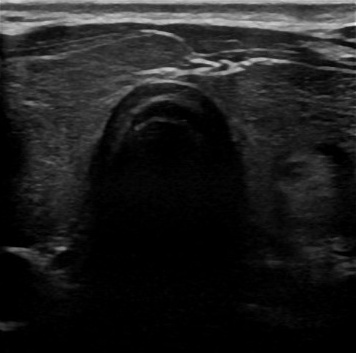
Grey-scale thyroid ultrasound image.
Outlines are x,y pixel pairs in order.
There is a thyroid nodule at [266,115,260,132,272,152,276,171,294,212,308,219,341,217,344,204,343,176,350,138,327,117,284,119]. Biopsy result: malignant.